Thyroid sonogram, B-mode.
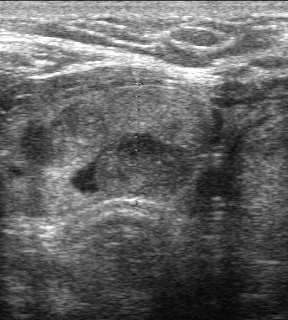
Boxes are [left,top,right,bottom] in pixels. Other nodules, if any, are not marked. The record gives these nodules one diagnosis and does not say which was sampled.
nodule 1: [12,103,107,172]
nodule 2: [71,132,195,202]
diagnosis: benign (for the image as a whole)